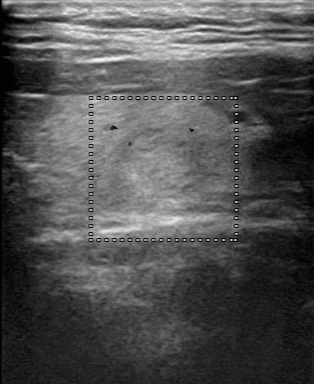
Still image from a thyroid ultrasound examination.
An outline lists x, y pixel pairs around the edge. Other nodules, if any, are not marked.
{"nodules": [{"outline": [221, 147, 205, 129, 165, 110, 123, 111, 108, 119, 80, 149, 74, 165, 73, 190, 86, 211, 103, 216, 146, 216, 185, 209, 208, 198, 216, 189, 223, 167]}], "biopsy": "benign"}